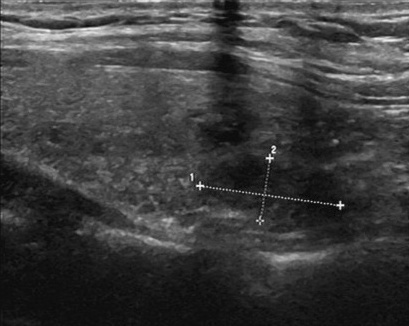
B-mode thyroid ultrasound.
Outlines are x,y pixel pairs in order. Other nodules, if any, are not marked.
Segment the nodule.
[199,183,202,197,223,215,275,230,289,230,318,222,342,206,342,197,330,176,300,158,285,155,237,156,213,166]
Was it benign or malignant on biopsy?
Benign.